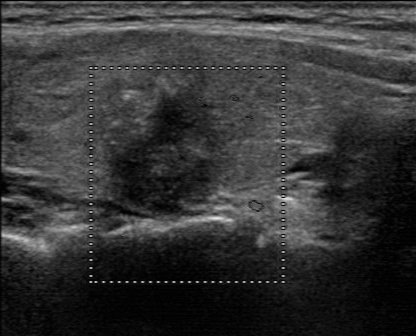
Ultrasound image of the thyroid gland.
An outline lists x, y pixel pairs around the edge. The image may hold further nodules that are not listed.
A thyroid nodule, benign on biopsy, at [114, 88, 107, 96, 103, 117, 103, 171, 111, 190, 133, 210, 144, 214, 186, 216, 212, 209, 230, 183, 232, 160, 228, 127, 207, 96, 194, 91, 148, 85].